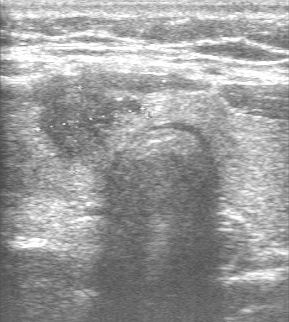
Still image from a thyroid ultrasound examination.
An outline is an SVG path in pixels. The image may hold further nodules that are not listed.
A thyroid nodule, malignant on biopsy, at M43 97L34 115L36 132L64 170L85 169L97 175H110L125 152L126 141L146 106L134 93L114 97L108 95L103 87L84 86L79 83Z.